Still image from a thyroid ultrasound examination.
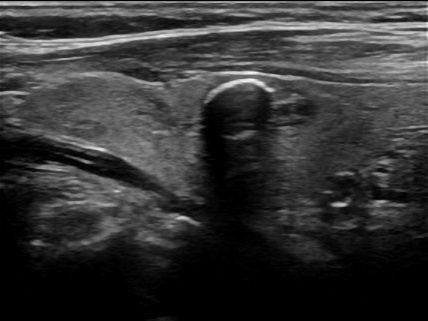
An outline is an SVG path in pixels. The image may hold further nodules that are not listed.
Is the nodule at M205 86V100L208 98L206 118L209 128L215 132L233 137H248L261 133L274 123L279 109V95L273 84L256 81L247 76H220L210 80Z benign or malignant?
Cytology from needle biopsy was benign.